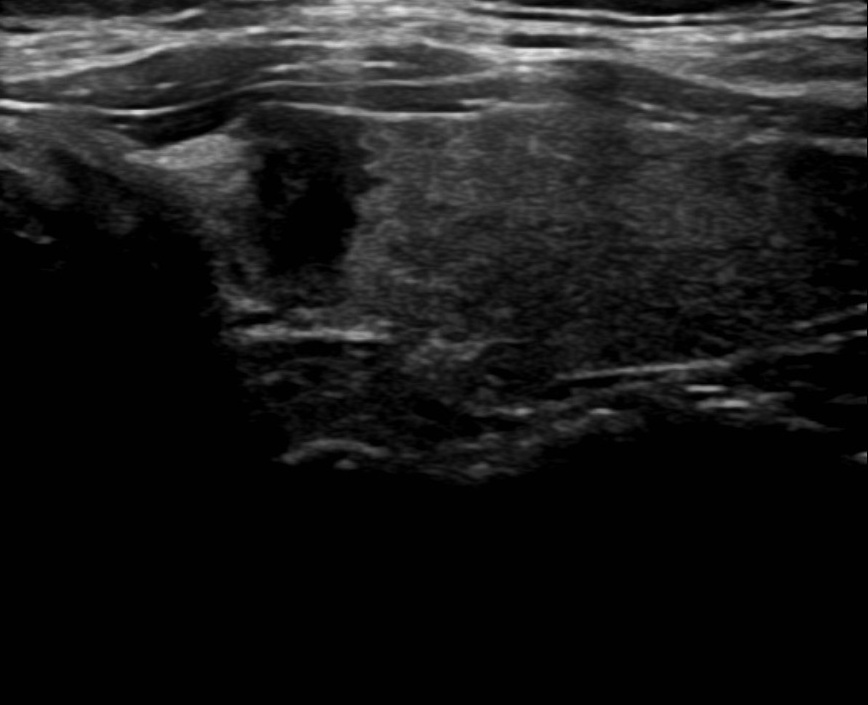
B-mode ultrasound of the thyroid.
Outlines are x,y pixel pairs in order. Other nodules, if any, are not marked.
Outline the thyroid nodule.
[245,116,239,126,242,147,256,161,249,169,256,194,249,241,256,264,322,292,344,290,350,266,364,246,370,201,387,150,376,126,331,112,253,112]
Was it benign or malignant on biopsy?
Malignant.